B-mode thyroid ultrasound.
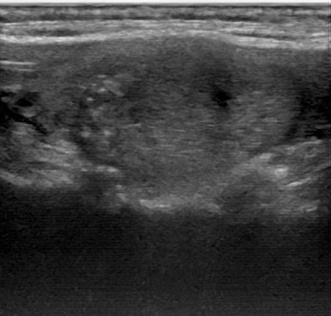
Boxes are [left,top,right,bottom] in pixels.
Nodule: [73,57,301,175]
Biopsy result: malignant